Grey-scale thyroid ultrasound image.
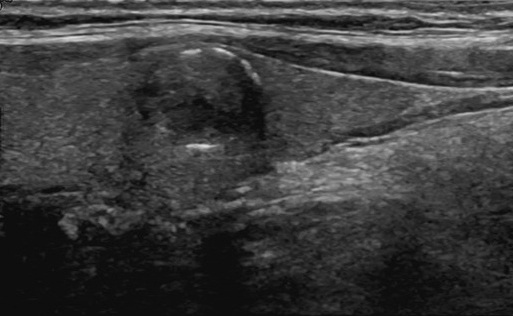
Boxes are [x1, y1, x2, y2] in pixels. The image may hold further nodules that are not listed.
{"nodules": [{"box": [133, 46, 269, 151]}], "biopsy": "benign"}